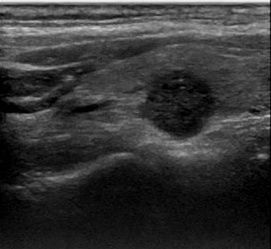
Still image from a thyroid ultrasound examination.
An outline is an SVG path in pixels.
A thyroid nodule, malignant on biopsy, at M148 73L135 98L134 109L136 116L145 121L156 133L171 139L190 142L203 137L218 113L219 95L216 86L206 76L189 69L162 67Z. Its width is about a third of the image's.